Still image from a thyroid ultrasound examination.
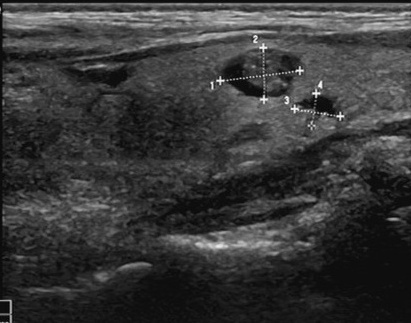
Calipers have been placed.
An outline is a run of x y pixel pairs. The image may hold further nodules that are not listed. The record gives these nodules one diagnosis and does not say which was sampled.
nodule 1: 220 76 228 86 254 98 283 94 292 85 296 75 295 61 286 55 274 50 255 47 240 51 224 67
nodule 2: 333 98 327 93 320 91 309 92 301 96 296 104 297 123 302 127 314 127 335 121 338 109
diagnosis: benign (for the image as a whole)